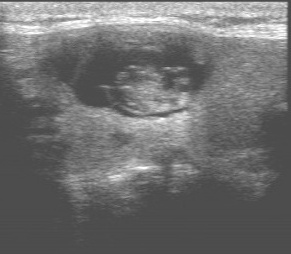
B-mode thyroid ultrasound.
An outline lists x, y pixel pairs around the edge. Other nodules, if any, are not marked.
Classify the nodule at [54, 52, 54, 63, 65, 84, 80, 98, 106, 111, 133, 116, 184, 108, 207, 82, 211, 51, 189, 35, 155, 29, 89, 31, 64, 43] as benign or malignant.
Benign.